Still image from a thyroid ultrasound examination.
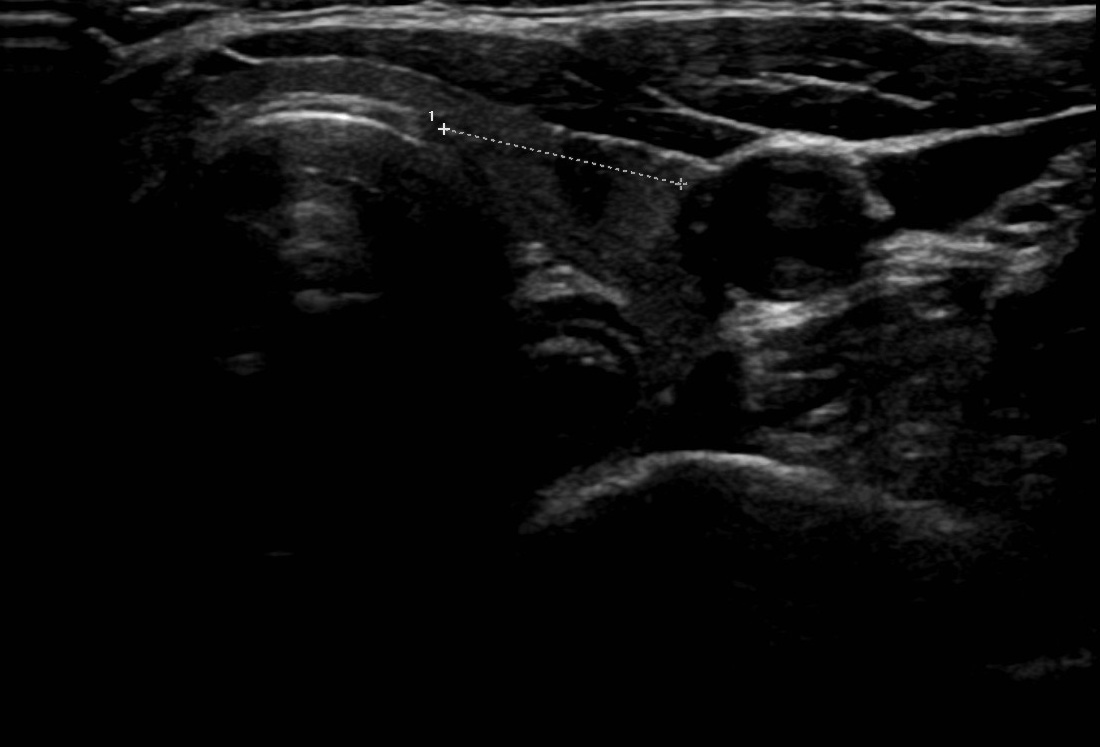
Calipers have been placed.
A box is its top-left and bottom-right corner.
nodule: (548, 134), (621, 225)
diagnosis: benign